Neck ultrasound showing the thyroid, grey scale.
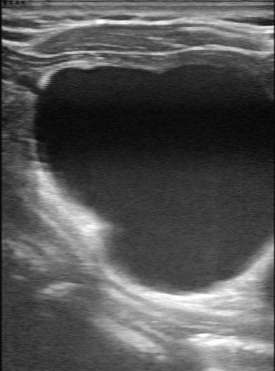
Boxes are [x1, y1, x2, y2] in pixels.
nodule: [36, 65, 273, 292]
biopsy: benign